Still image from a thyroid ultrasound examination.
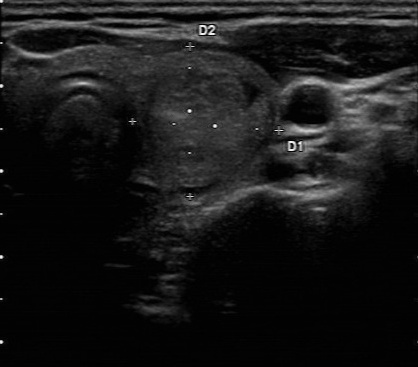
The image carries calipers.
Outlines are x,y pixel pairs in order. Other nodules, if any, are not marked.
Benign nodule (needle biopsy): [240,73,175,69,155,81,147,102,143,144,148,163,164,187,195,197,242,171,261,147,275,121,276,102,260,84].